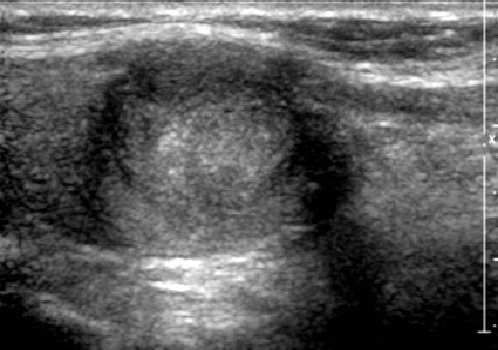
Still image from a thyroid ultrasound examination.
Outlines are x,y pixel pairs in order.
The nodule is at [0,109,0,204,17,233,50,257,199,282,307,260,381,174,369,131,314,62,232,38,129,38,45,67]. Cytology from needle biopsy was malignant.